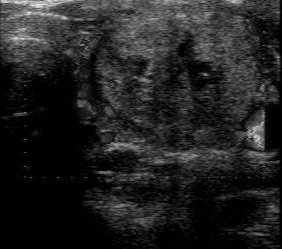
Thyroid sonogram, B-mode.
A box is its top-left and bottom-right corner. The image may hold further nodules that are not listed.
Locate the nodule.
(92, 3), (257, 151)
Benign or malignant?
Benign.